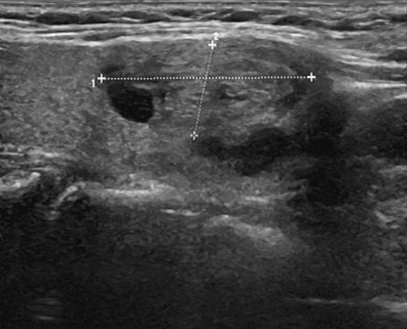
B-mode thyroid ultrasound.
Calipers are visible.
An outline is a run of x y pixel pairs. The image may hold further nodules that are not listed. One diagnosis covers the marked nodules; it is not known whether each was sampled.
nodule 1: 94 56 101 101 121 120 149 120 164 108 164 70 156 54 124 50 122 45
nodule 2: 175 125 193 136 213 138 259 131 288 109 299 92 301 77 286 67 253 56 207 56 188 60 173 83
diagnosis: benign (for the image as a whole)